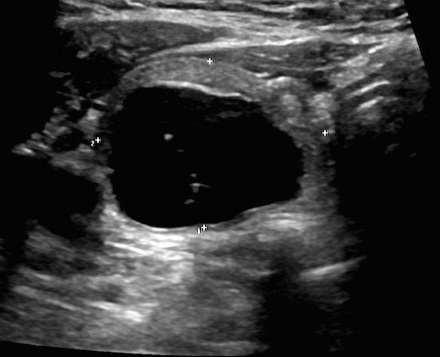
Neck ultrasound showing the thyroid, grey scale.
Calipers are visible.
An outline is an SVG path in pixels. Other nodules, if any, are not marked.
Malignant nodule (needle biopsy): M99 111L95 145L117 215L139 225L189 234L246 225L311 201L322 181L324 143L277 102L245 88H221L174 76L154 78L117 93Z.